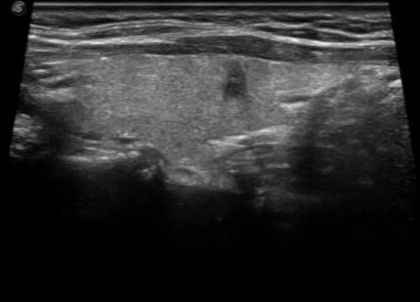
B-mode ultrasound of the thyroid.
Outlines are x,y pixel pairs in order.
Malignant nodule: [217,64,224,73,220,78,219,89,221,92,230,98,247,98,247,84,245,73,238,57,229,58].